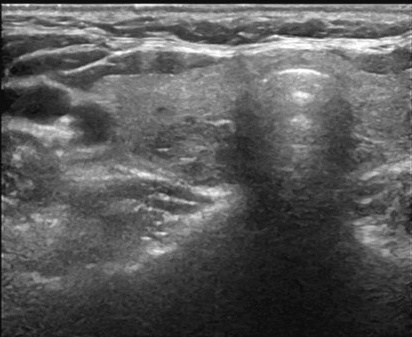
B-mode ultrasound of the thyroid.
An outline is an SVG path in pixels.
Findings: A nodule is marked at M152 131L150 156L195 180L216 184L225 179L232 169L236 154V142L231 115L228 112L217 109H190Z.
Cytology: benign.